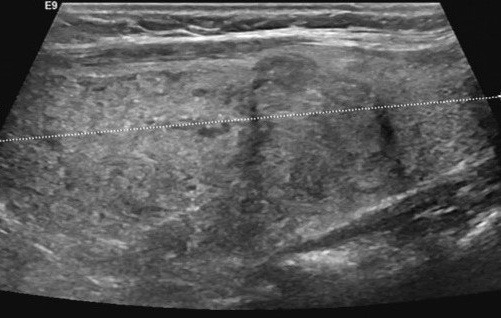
B-mode ultrasound of the thyroid.
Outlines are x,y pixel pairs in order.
A nodule is marked at [223,87,221,102,232,106,237,121,236,145,223,169,250,186,262,203,290,218,346,215,409,191,416,182,404,157,392,155,397,140,390,107,370,82,332,72,301,53,271,50,252,63,248,83,231,81]. It spans about two fifths of the image width. Biopsy result: benign.